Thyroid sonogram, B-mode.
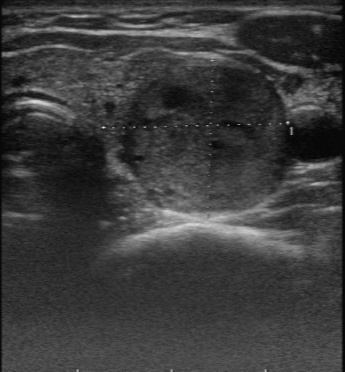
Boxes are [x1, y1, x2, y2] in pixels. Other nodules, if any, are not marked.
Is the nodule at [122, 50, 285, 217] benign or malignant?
Benign.